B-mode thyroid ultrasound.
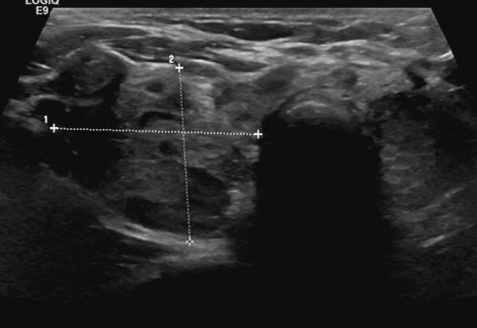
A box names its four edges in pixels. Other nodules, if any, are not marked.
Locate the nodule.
left=49, top=62, right=255, bottom=239
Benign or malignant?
It was benign on biopsy.